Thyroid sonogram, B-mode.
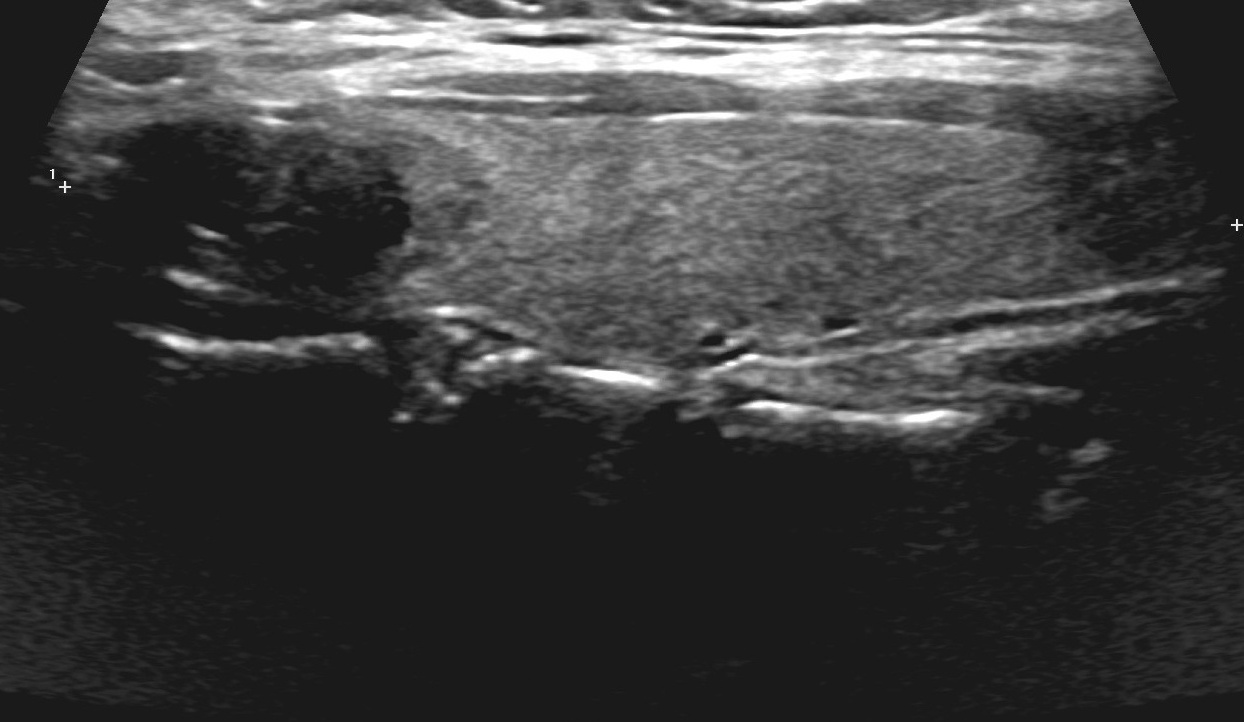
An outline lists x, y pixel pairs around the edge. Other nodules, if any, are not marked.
{"nodules": [{"outline": [64, 173, 64, 215, 128, 271, 211, 297, 353, 304, 461, 249, 484, 193, 479, 160, 463, 140, 318, 110, 118, 126, 88, 141]}], "biopsy": "benign"}